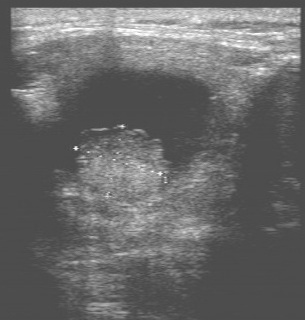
B-mode ultrasound of the thyroid.
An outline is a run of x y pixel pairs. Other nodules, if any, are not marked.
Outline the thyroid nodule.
224 92 198 72 140 59 95 67 80 75 44 120 47 149 60 178 95 200 128 204 163 198 186 186 209 157 224 116
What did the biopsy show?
Cytology from needle biopsy was benign.